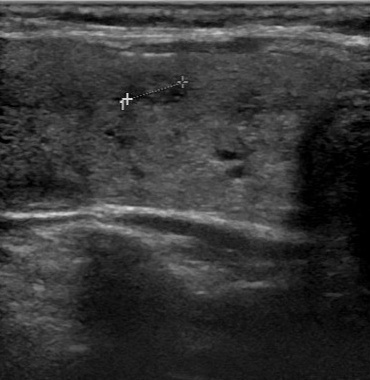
B-mode ultrasound of the thyroid.
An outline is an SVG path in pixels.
Finding: There is a thyroid nodule at M185 82L180 74L173 71L158 69L151 66L134 67L129 70L114 87L109 99L113 104H129L147 109L167 110L173 108L183 98Z.
Biopsy outcome: benign.